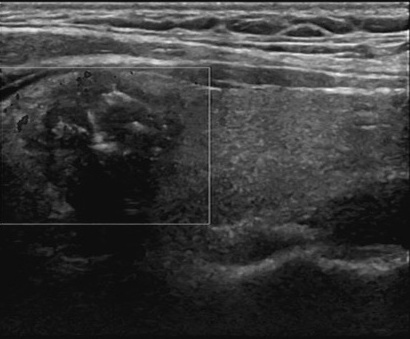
Still image from a thyroid ultrasound examination.
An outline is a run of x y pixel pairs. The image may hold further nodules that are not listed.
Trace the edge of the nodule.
41 84 24 100 17 117 18 142 35 180 62 203 92 218 129 220 161 204 182 183 184 129 177 105 167 91 123 75 95 72
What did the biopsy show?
Malignant.